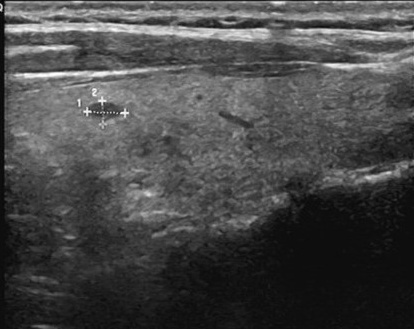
B-mode thyroid ultrasound.
The image carries calipers.
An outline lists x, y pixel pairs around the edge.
A small thyroid nodule at [86, 107, 86, 115, 106, 120, 115, 118, 125, 112, 123, 106, 115, 102, 103, 101, 100, 99, 92, 101], recorded as benign.